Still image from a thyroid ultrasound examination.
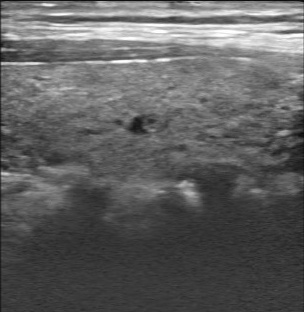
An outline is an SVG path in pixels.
A thyroid nodule, benign on biopsy, at M304 91L293 73L237 55L64 62L6 89L0 110V161L17 173L102 189L273 179L304 163Z.